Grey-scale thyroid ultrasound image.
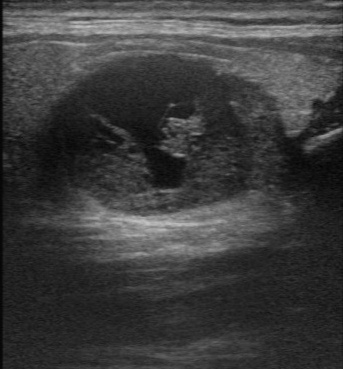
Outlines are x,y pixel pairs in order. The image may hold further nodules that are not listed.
Finding: A focal thyroid nodule is seen at [50,108,49,145,63,172,86,194,122,213,213,208,268,184,281,167,281,114,269,97,186,59,126,57,91,65,70,79].
Biopsy outcome: benign.